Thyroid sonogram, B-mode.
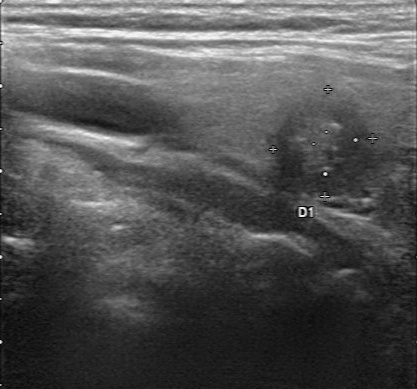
Calipers are visible.
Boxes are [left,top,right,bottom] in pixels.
Location: [271,88,378,201]
Cytology: malignant